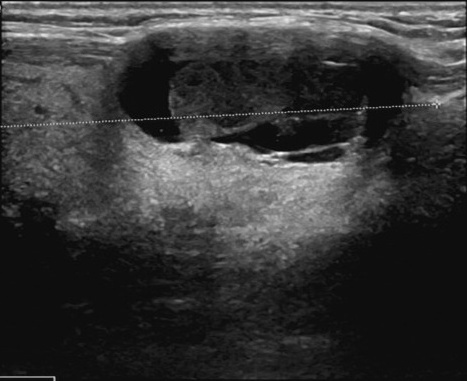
Neck ultrasound showing the thyroid, grey scale.
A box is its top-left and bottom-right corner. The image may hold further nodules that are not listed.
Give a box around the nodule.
(112, 30), (418, 170)
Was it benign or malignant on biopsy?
Benign.